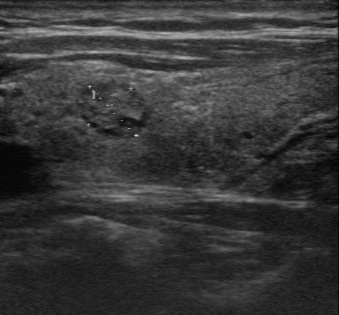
B-mode thyroid ultrasound.
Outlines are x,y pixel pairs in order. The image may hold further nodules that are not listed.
A nodule is marked at [81,87,78,101,78,110,81,119,100,130,117,134,131,133,149,125,154,113,150,104,140,93,130,88,96,84]. Cytology from needle biopsy was benign.